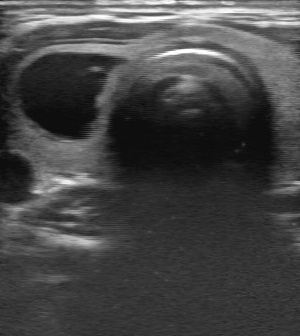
B-mode ultrasound of the thyroid.
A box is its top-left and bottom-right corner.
The nodule is at (17, 49), (129, 139). Biopsy result: benign.